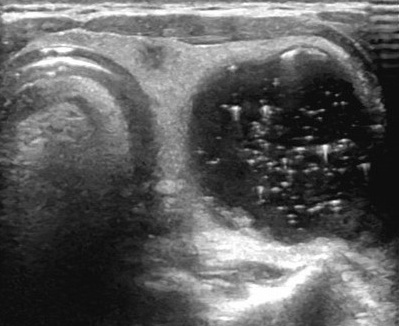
Thyroid sonogram, B-mode.
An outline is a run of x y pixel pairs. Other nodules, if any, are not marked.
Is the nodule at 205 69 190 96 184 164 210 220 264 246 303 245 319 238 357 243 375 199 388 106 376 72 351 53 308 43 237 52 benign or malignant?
Benign.